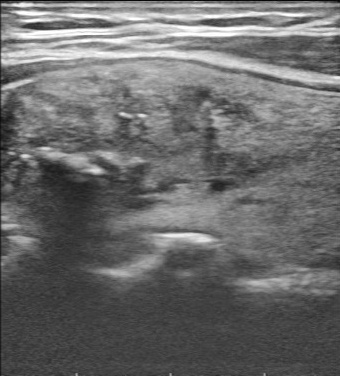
Grey-scale thyroid ultrasound image.
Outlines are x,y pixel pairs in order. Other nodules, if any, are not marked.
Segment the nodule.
[1,208,24,236,85,238,297,172,324,155,333,131,326,109,252,79,181,66,46,74,22,80,0,103]
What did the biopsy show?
Malignant.